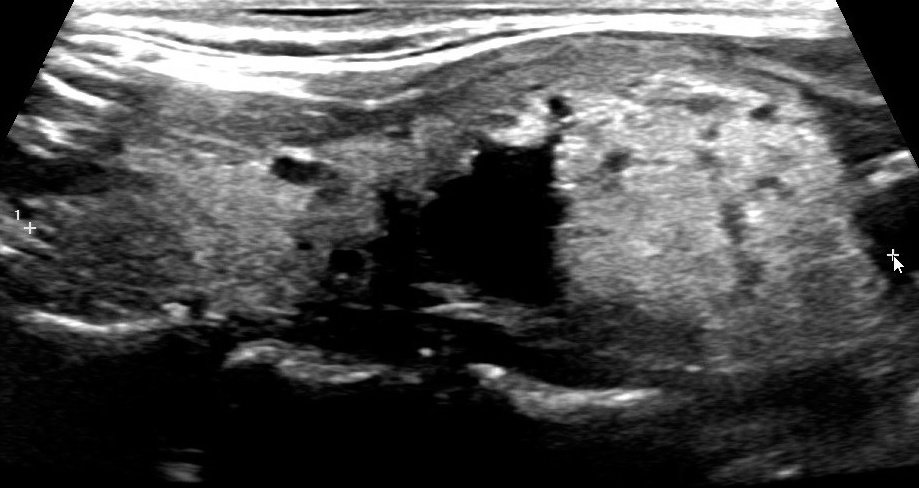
Grey-scale thyroid ultrasound image.
The image carries calipers.
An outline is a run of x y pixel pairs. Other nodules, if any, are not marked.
A focal thyroid nodule is seen at 709 333 597 295 563 264 557 224 576 201 557 187 557 159 581 121 576 98 416 114 307 144 314 156 273 150 274 172 315 188 285 224 295 241 246 303 278 311 284 340 377 365 498 367 618 393 631 378 705 363. It was benign on biopsy.